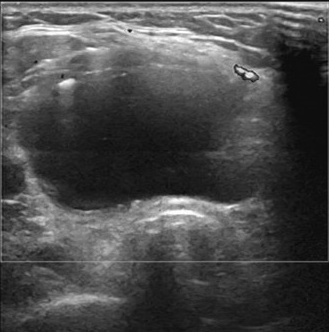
Ultrasound image of the thyroid gland.
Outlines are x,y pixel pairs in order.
Ultrasound: There is a thyroid nodule at [21,101,27,167,44,196,72,209,145,199,226,203,255,191,239,88,203,65,136,49,95,48,62,63].
Biopsy: benign.